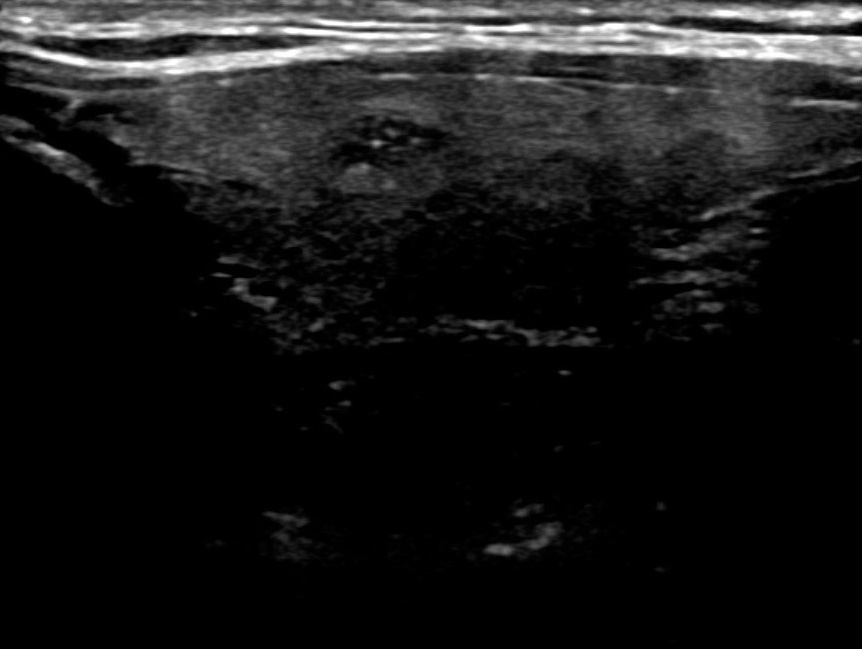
Still image from a thyroid ultrasound examination.
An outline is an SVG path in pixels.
A nodule is marked at M135 164L301 446L550 464L630 444L704 384L756 307L760 167L714 129L525 155L374 107L248 173Z. Cytology from needle biopsy was benign.